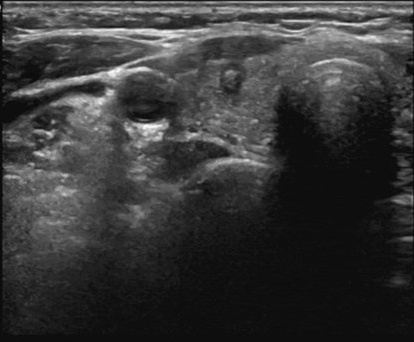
Thyroid sonogram, B-mode.
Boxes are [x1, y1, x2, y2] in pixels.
Malignant nodule: [219, 60, 247, 96].